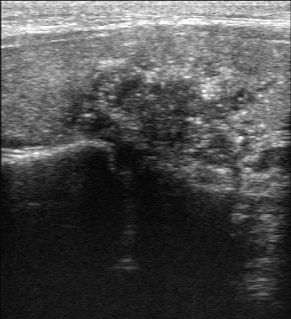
B-mode ultrasound of the thyroid.
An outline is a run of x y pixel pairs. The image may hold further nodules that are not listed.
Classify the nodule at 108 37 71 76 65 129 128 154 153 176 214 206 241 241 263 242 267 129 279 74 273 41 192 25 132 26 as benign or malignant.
It was malignant on biopsy.